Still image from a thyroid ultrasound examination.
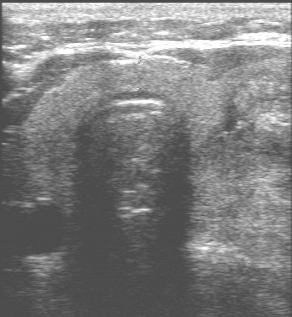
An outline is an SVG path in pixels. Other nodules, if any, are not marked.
A focal thyroid nodule is seen at M244 74L234 79L230 101V126L241 141L255 151L275 152L286 146L290 133V105L286 86L282 78L268 70Z. It was benign on biopsy.